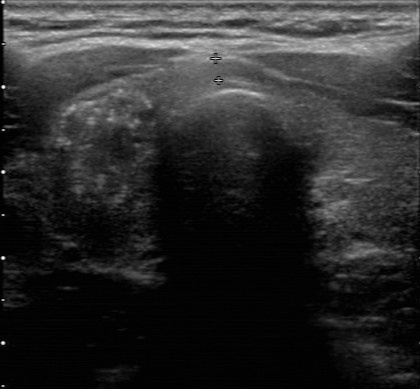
B-mode ultrasound of the thyroid.
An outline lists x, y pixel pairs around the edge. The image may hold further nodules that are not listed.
A thyroid nodule, malignant on biopsy, at [123, 80, 108, 89, 83, 94, 61, 109, 50, 145, 67, 157, 68, 192, 77, 202, 119, 209, 154, 183, 152, 173, 160, 161, 155, 138, 159, 113, 149, 95]. It spans about a quarter of the image width.